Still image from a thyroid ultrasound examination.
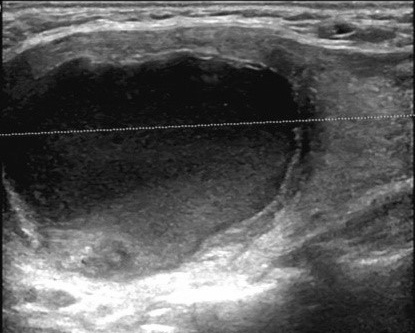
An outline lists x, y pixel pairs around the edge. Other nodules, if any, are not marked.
{"nodules": [{"outline": [3, 63, 3, 195, 13, 235, 31, 261, 56, 274, 116, 285, 238, 265, 261, 234, 297, 214, 306, 188, 327, 170, 320, 89, 337, 68, 288, 47, 235, 56, 122, 42, 56, 63, 25, 53]}], "biopsy": "benign"}